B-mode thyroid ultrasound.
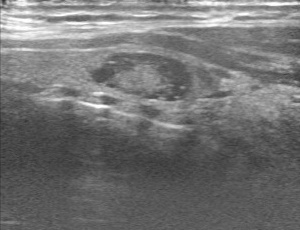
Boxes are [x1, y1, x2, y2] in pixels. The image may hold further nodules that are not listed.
{"nodules": [{"box": [92, 50, 191, 99]}], "biopsy": "benign"}